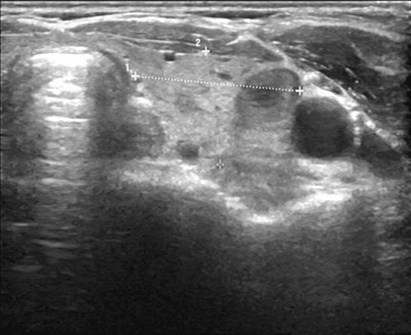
B-mode ultrasound of the thyroid.
Calipers are visible.
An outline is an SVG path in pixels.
Thyroid nodule: M299 71L290 67L269 68L242 79L233 95L231 114L235 122L245 130H251L287 121L292 104L304 88V80Z. Its width is about a sixth of the image's. Biopsy result: benign.